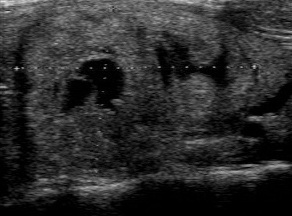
B-mode thyroid ultrasound.
Calipers are visible.
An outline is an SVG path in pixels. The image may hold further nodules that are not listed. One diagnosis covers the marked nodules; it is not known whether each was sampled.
There are two marked nodules (left to right): M120 60L115 58L94 57L81 60L64 69L58 74L54 82L52 94L54 109L62 115H80L92 110L111 108L121 98L124 90V68Z; M158 36L156 41L157 59L163 91H172L190 77H204L216 94L223 96L229 94L232 88V48L229 43L177 28L167 29Z. The diagnosis recorded for this image is benign.